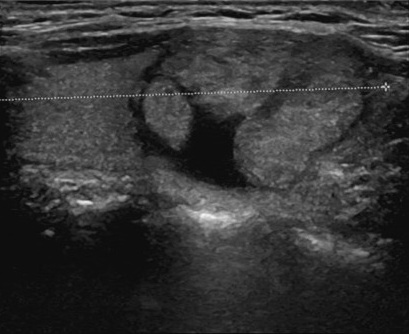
B-mode thyroid ultrasound.
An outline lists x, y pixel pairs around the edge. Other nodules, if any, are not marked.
{"nodules": [{"outline": [180, 33, 137, 80, 128, 108, 132, 134, 144, 154, 194, 180, 241, 191, 287, 190, 348, 137, 369, 109, 369, 63, 346, 39, 235, 25]}], "biopsy": "benign"}